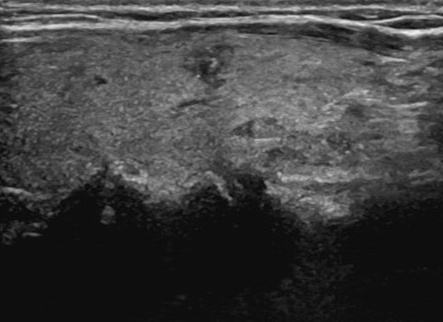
Grey-scale thyroid ultrasound image.
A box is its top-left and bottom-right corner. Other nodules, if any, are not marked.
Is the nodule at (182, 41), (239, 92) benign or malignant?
Benign.